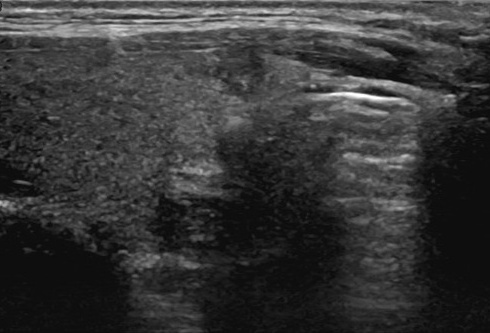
B-mode thyroid ultrasound.
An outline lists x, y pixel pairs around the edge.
A focal thyroid nodule is seen at [209, 48, 205, 61, 206, 78, 219, 82, 221, 84, 220, 90, 225, 95, 238, 98, 245, 104, 255, 100, 265, 79, 274, 71, 274, 64, 267, 56, 270, 45, 222, 42]. Its width is about an eighth of the image's. Malignant on needle biopsy.